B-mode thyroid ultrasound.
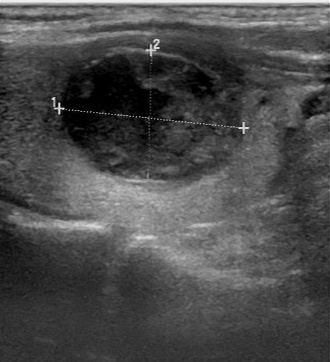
Calipers have been placed.
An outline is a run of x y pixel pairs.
Biopsy-proven benign nodule at 76 53 59 88 59 122 71 149 89 172 151 191 174 192 215 170 237 146 246 77 231 56 192 42 144 40 100 43.